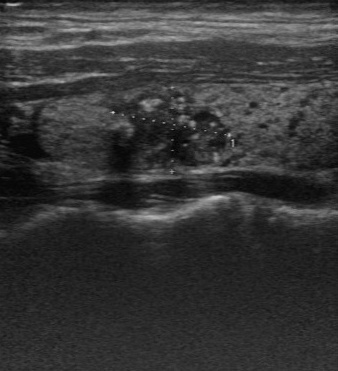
Still image from a thyroid ultrasound examination.
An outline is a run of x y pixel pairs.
Location: 86 100 107 110 102 126 107 149 102 171 127 178 183 175 228 165 249 151 215 113 210 102 171 85 113 87
Cytology: malignant